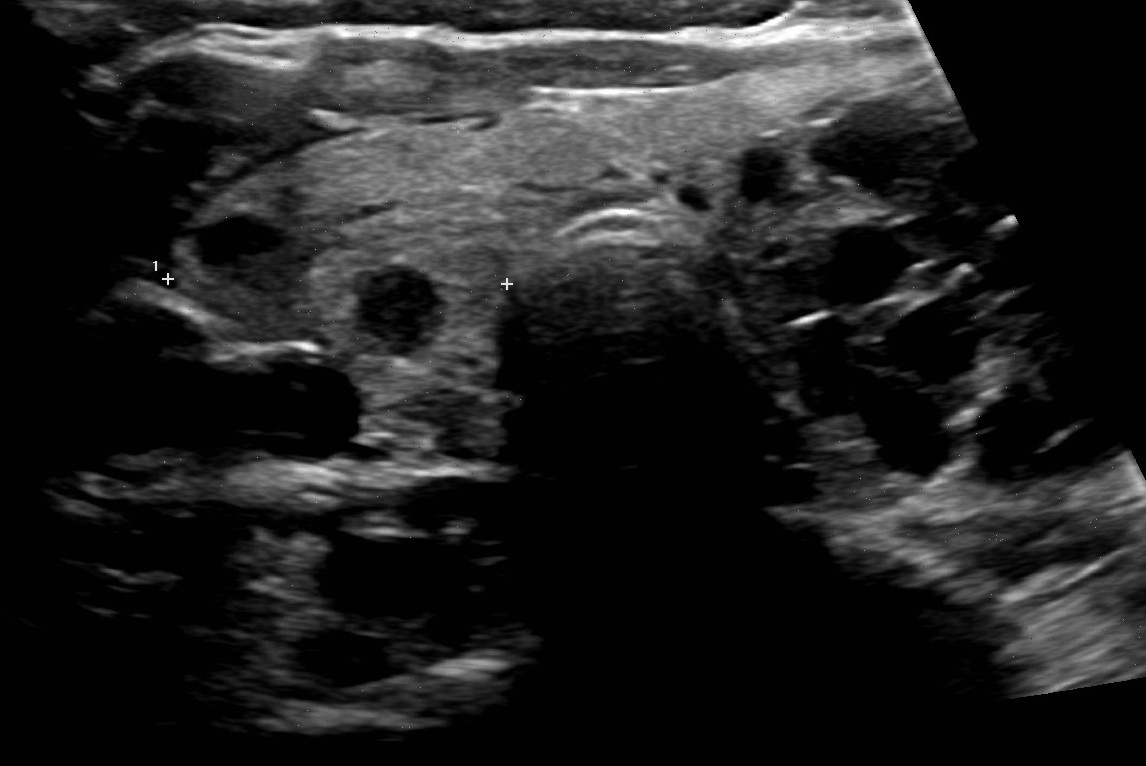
Neck ultrasound showing the thyroid, grey scale.
The image carries calipers.
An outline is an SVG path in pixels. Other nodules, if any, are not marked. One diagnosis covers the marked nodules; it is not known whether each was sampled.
Ultrasound: Two nodules are marked, from left to right: M438 271L412 258L368 261L348 273L350 318L365 352L418 357L446 342L456 307Z; M818 85L671 176L690 251L778 420L877 477L942 492L974 428L1039 351L1048 313L1018 210L981 134L875 85Z.
Diagnosis: malignant, recorded for the image as a whole.